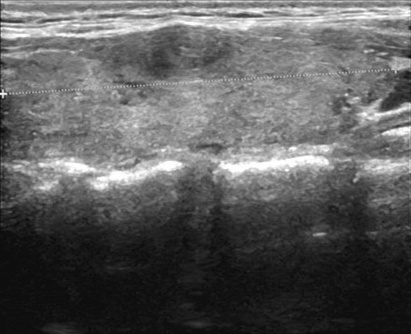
Still image from a thyroid ultrasound examination.
Calipers have been placed.
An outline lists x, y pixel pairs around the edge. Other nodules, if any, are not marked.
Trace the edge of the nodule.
[228, 41, 188, 28, 169, 27, 105, 39, 94, 55, 97, 68, 117, 103, 149, 106, 169, 101, 182, 90, 212, 81, 227, 72, 235, 59]
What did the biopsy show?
Benign.